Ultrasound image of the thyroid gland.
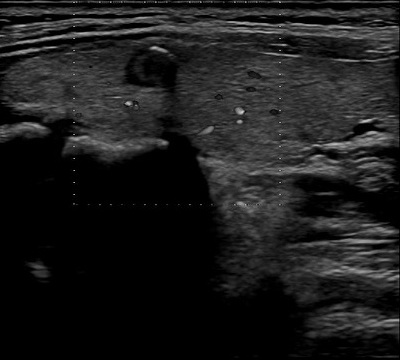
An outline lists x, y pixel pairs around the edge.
There is a thyroid nodule at [125, 61, 121, 71, 124, 81, 132, 87, 145, 91, 167, 92, 177, 86, 182, 73, 178, 56, 172, 51, 156, 45, 144, 47, 136, 51]. Biopsy result: benign.